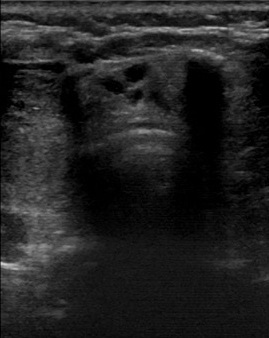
Neck ultrasound showing the thyroid, grey scale.
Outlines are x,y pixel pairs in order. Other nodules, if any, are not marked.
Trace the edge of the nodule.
[175,107,170,88,168,64,158,60,128,63,110,72,87,78,80,86,85,95,97,107,110,113,158,118,172,114]
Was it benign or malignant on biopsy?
Benign.